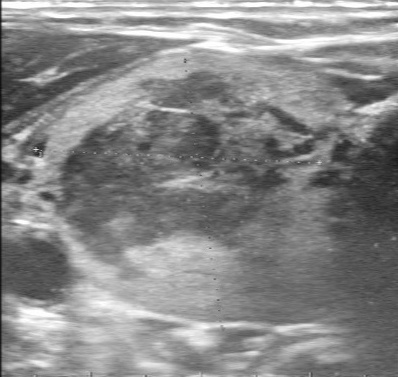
Neck ultrasound showing the thyroid, grey scale.
Calipers are visible.
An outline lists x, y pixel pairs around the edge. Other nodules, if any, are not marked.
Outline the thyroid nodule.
[361, 145, 339, 121, 310, 121, 285, 107, 279, 80, 259, 66, 150, 72, 128, 82, 120, 103, 89, 124, 33, 193, 111, 279, 143, 293, 194, 304, 295, 305, 321, 299, 347, 274]
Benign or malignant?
Biopsy result: malignant.